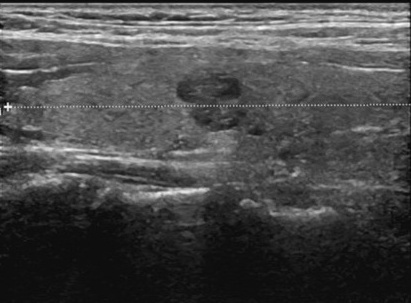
Still image from a thyroid ultrasound examination.
Calipers are visible.
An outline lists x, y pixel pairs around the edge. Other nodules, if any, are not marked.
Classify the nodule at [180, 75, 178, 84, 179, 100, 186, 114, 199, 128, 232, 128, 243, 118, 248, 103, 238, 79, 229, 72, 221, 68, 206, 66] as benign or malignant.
It was benign on biopsy.